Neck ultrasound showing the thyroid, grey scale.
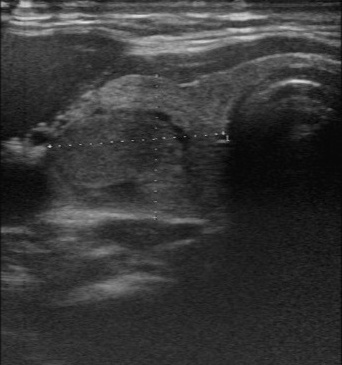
Calipers have been placed.
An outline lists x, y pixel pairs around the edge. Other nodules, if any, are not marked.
The nodule is at [55, 121, 46, 165, 76, 207, 154, 220, 207, 220, 225, 212, 229, 139, 219, 126, 155, 101, 111, 95, 90, 96]. Needle biopsy: benign.